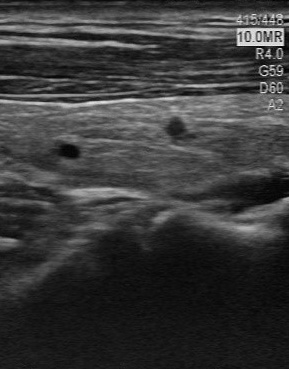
Neck ultrasound showing the thyroid, grey scale.
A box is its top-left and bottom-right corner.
A focal thyroid nodule is seen at (167, 116), (190, 137). It is recorded as malignant.